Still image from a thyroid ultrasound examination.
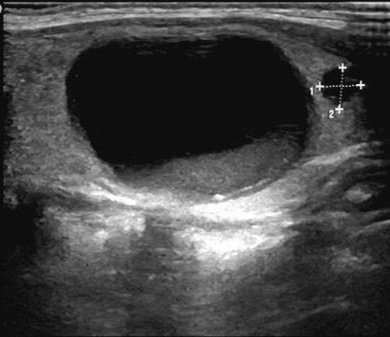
Calipers are visible.
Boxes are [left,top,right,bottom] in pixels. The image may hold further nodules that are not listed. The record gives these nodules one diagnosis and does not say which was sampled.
Ultrasound: Two nodules are marked, from left to right: [64,34,323,204]; [319,66,361,107].
Diagnosis: benign, recorded for the image as a whole.